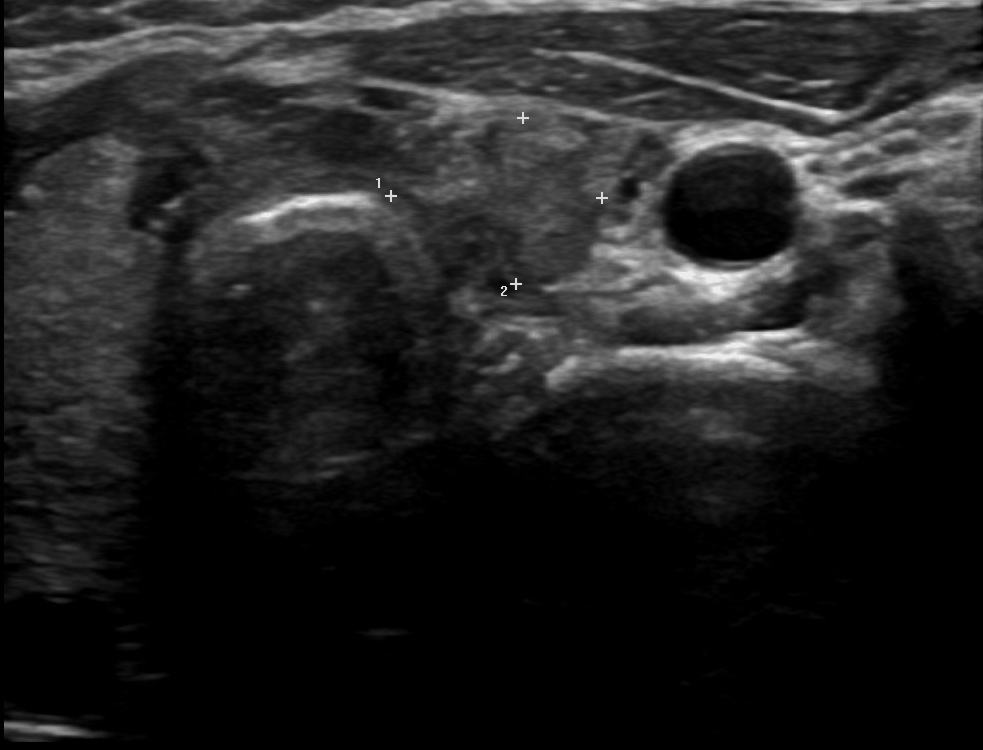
Thyroid sonogram, B-mode.
Calipers are visible.
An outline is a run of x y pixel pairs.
Benign nodule (needle biopsy): 121 158 125 222 160 239 256 194 343 183 391 199 462 267 512 288 569 275 589 255 608 197 602 171 556 121 384 86 294 86 174 110 141 126.